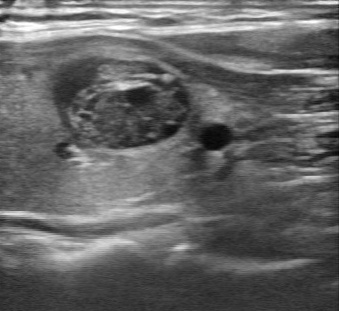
Grey-scale thyroid ultrasound image.
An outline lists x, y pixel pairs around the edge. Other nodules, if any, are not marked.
{"nodules": [{"outline": [51, 69, 48, 107, 63, 139, 80, 149, 128, 152, 159, 147, 180, 139, 197, 118, 196, 96, 187, 81, 157, 63, 79, 53, 65, 58]}], "biopsy": "benign"}